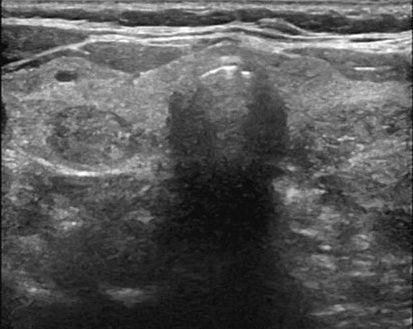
B-mode thyroid ultrasound.
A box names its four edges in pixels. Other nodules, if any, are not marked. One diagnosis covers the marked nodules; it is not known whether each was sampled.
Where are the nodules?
There are two marked nodules (left to right): left=41, top=104, right=160, bottom=170; left=292, top=97, right=413, bottom=206.
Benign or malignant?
The diagnosis recorded for this image is benign.